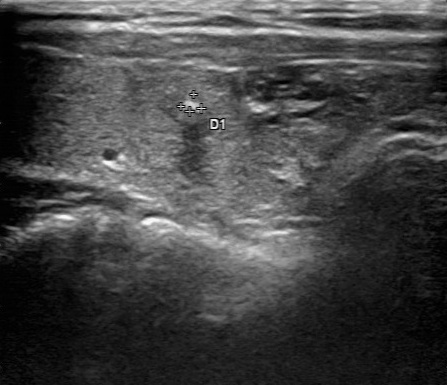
Thyroid sonogram, B-mode.
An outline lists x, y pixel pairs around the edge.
Benign nodule (needle biopsy): [171, 108, 181, 120, 200, 122, 226, 105, 246, 132, 269, 133, 252, 169, 314, 204, 341, 143, 358, 127, 406, 122, 447, 128, 447, 78, 423, 64, 276, 65, 247, 59, 217, 88, 188, 85].